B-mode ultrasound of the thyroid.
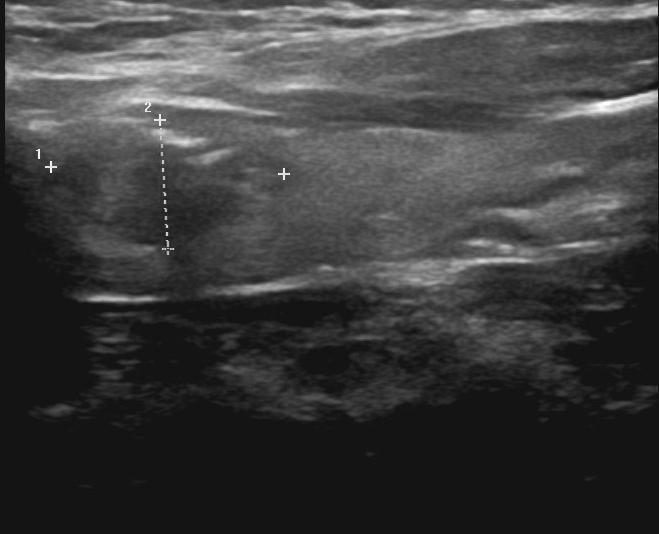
Calipers have been placed.
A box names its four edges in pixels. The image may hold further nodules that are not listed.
Benign nodule (needle biopsy): left=53, top=118, right=284, bottom=250.